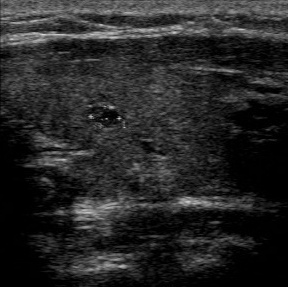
Neck ultrasound showing the thyroid, grey scale.
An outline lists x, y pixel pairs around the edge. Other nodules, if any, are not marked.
{"nodules": [{"outline": [88, 95, 85, 102, 85, 118, 101, 130, 109, 132, 113, 132, 122, 124, 124, 111, 121, 105, 113, 96, 100, 91]}], "biopsy": "malignant"}